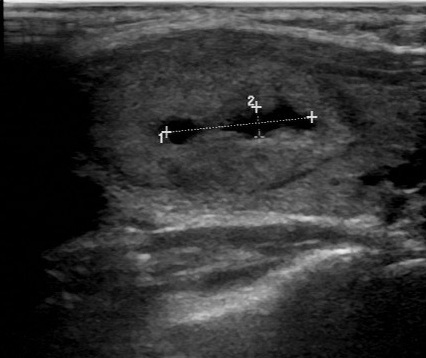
Still image from a thyroid ultrasound examination.
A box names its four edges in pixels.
Location: left=77, top=35, right=362, bottom=193
Cytology: benign